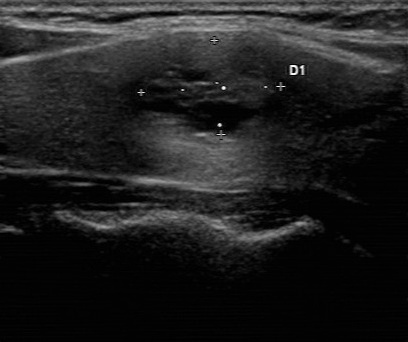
Neck ultrasound showing the thyroid, grey scale.
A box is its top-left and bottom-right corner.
Biopsy-proven benign nodule at (137, 61), (282, 141).